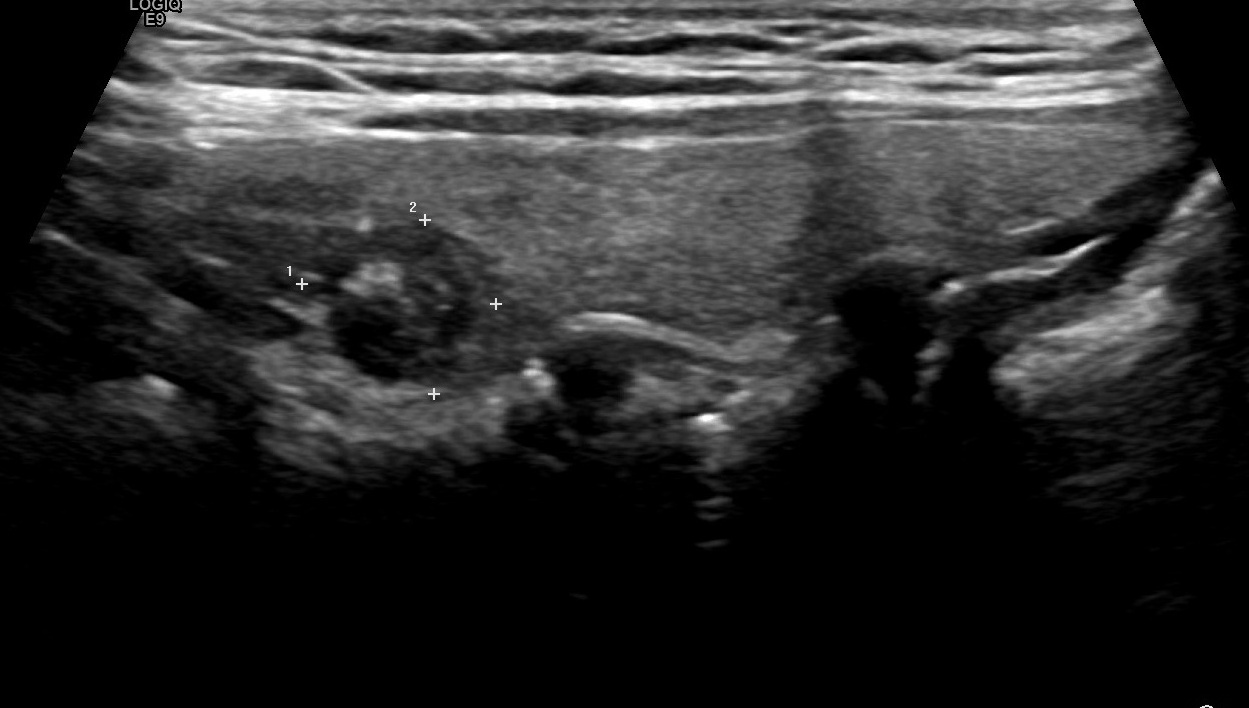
Still image from a thyroid ultrasound examination.
Calipers have been placed.
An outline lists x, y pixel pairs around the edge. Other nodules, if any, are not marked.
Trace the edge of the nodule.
[327, 222, 306, 253, 298, 280, 320, 318, 329, 347, 350, 371, 380, 385, 466, 392, 499, 368, 513, 322, 499, 252, 471, 241, 457, 226, 424, 219, 368, 226]
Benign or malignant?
Malignant on needle biopsy.